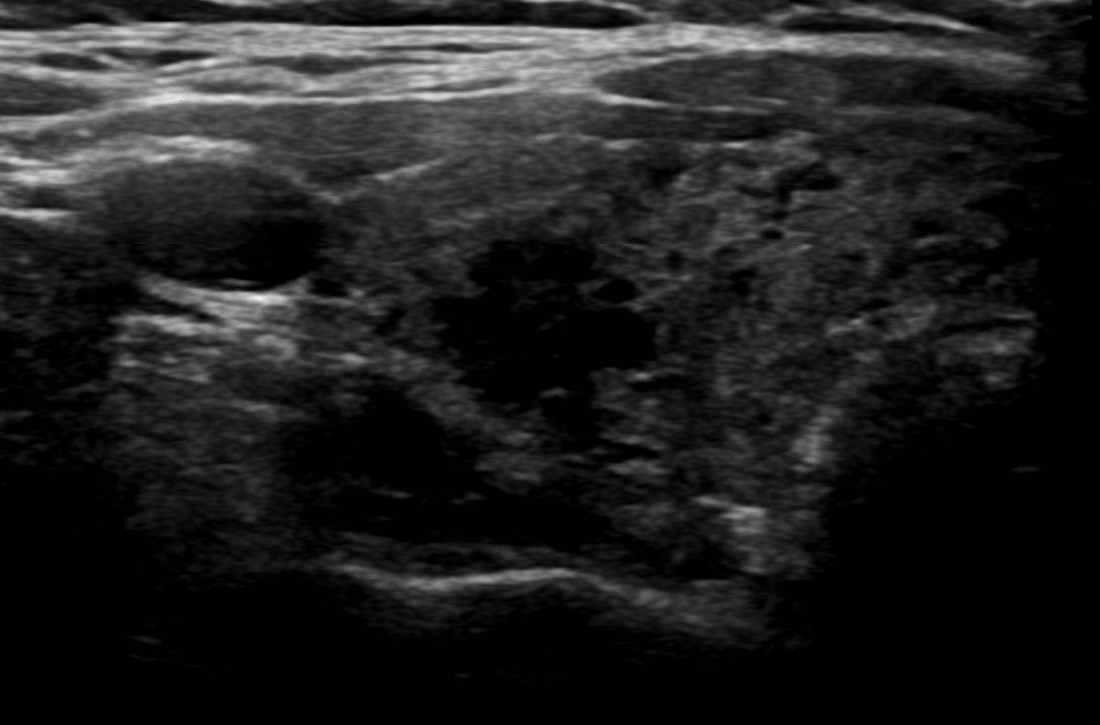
Thyroid sonogram, B-mode.
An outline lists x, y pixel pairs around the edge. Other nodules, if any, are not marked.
A nodule is marked at [428, 264, 422, 343, 468, 413, 506, 442, 558, 457, 613, 457, 649, 416, 666, 341, 633, 276, 572, 217, 502, 228]. Needle biopsy: malignant.